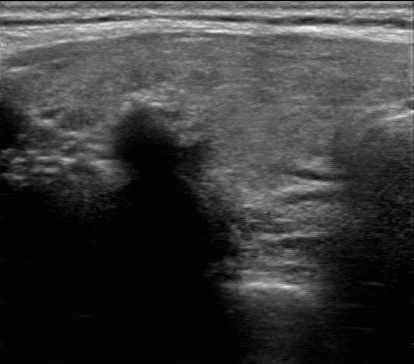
B-mode thyroid ultrasound.
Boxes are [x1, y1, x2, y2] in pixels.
Malignant nodule (needle biopsy): [106, 85, 211, 171]. Its width is about a quarter of the image's.